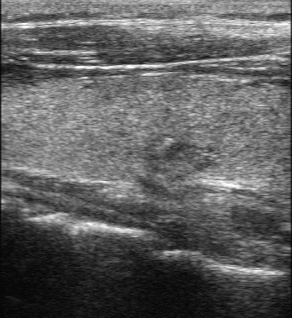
B-mode thyroid ultrasound.
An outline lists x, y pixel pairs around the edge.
Malignant nodule (needle biopsy): [125, 175, 131, 182, 153, 196, 179, 201, 190, 195, 192, 184, 197, 176, 216, 165, 222, 167, 224, 157, 216, 145, 191, 132, 156, 129, 149, 133, 134, 160, 126, 167].